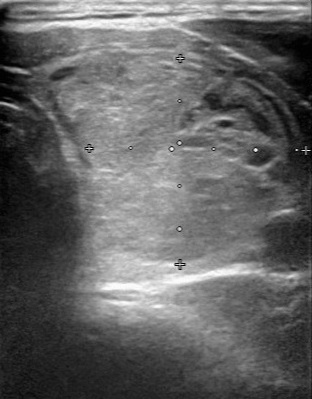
Thyroid sonogram, B-mode.
The image carries calipers.
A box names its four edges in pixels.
The nodule is at left=29, top=43, right=312, bottom=269. It was benign on biopsy.